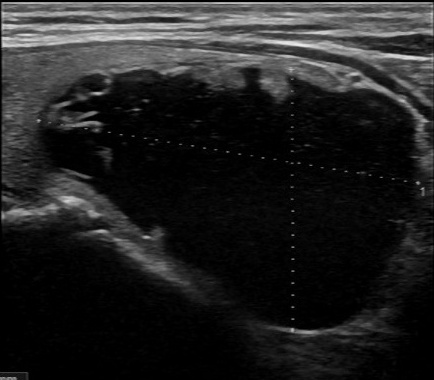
B-mode ultrasound of the thyroid.
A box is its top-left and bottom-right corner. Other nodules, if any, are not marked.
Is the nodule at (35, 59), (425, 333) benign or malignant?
Benign.